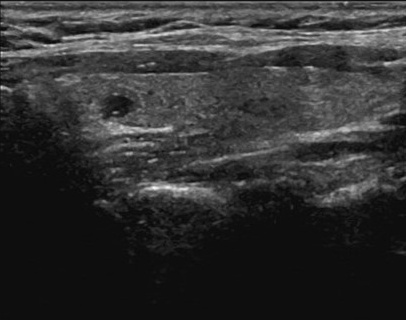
Thyroid sonogram, B-mode.
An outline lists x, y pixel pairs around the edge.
Finding: A focal thyroid nodule is seen at [140, 105, 133, 97, 119, 92, 108, 93, 96, 100, 96, 117, 104, 123, 124, 120, 133, 115]. It spans about a tenth of the image width.
Diagnosis on record: benign.